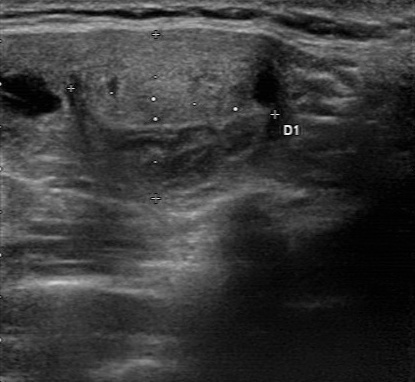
Still image from a thyroid ultrasound examination.
Calipers have been placed.
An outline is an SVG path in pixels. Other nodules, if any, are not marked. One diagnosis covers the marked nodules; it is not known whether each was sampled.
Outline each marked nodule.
Two nodules are marked, from left to right: M51 73L33 69L13 71L1 77L0 101L5 113L20 117H43L60 109L63 97L56 87Z; M250 71L254 94L265 104L285 103L292 99L290 73L272 63L262 65Z.
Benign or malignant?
The diagnosis recorded for this image is benign.